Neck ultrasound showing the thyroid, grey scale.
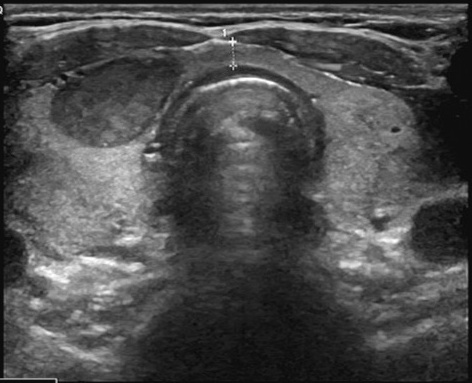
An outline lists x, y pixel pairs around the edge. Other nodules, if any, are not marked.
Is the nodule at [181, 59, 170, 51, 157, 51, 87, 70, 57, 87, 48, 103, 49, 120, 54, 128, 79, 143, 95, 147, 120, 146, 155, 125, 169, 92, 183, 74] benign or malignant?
Benign.